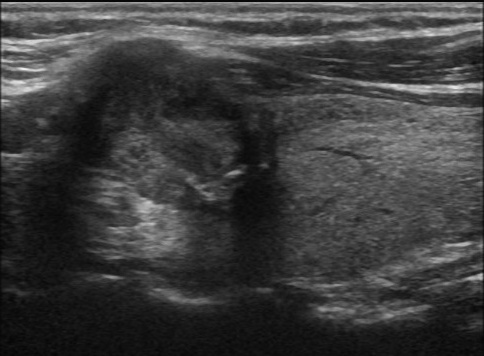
B-mode thyroid ultrasound.
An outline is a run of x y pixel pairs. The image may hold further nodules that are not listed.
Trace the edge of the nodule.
97 107 99 157 155 206 199 216 224 216 259 208 274 193 274 149 265 119 198 82 154 75 127 84 106 96
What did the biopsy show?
Biopsy result: malignant.